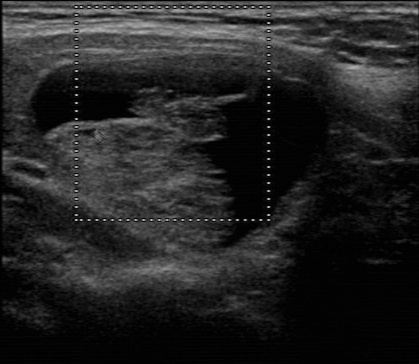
Still image from a thyroid ultrasound examination.
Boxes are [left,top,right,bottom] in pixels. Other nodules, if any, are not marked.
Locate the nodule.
[29,58,327,245]
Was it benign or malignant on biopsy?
Benign.